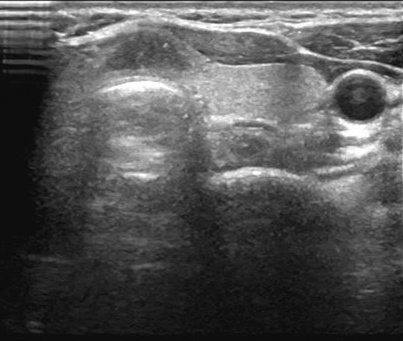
B-mode ultrasound of the thyroid.
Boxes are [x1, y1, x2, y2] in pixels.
nodule: [105, 31, 191, 71]
biopsy: malignant